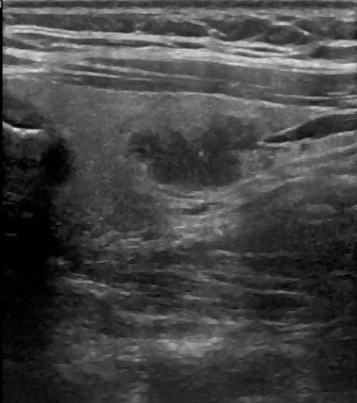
Still image from a thyroid ultrasound examination.
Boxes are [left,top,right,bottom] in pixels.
Benign nodule (needle biopsy): [124,115,260,192].